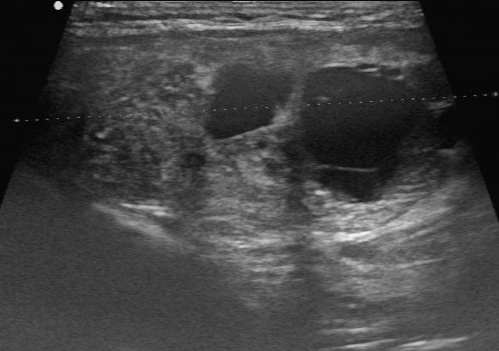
Thyroid sonogram, B-mode.
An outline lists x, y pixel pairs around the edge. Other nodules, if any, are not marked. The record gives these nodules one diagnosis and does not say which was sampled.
{"nodules": [{"outline": [297, 78, 279, 63, 274, 65, 257, 56, 226, 59, 216, 74, 203, 112, 203, 138, 256, 144, 287, 119, 298, 97]}, {"outline": [407, 60, 308, 60, 299, 116, 307, 160, 337, 190, 357, 197, 382, 194, 403, 166, 417, 138, 423, 109, 422, 79]}], "recorded_diagnosis": "benign"}